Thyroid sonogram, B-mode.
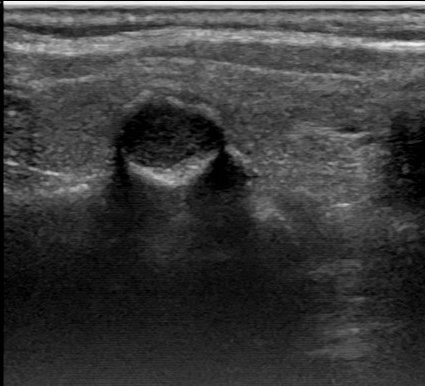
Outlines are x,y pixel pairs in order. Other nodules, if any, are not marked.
Finding: A nodule is marked at [137,96,121,108,115,126,114,150,121,170,131,183,151,193,182,197,200,188,216,172,222,156,221,130,215,111,183,93,160,90].
Biopsy outcome: benign.